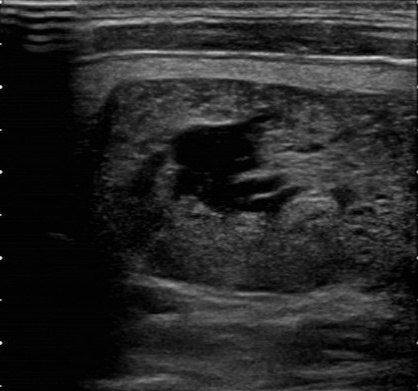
Still image from a thyroid ultrasound examination.
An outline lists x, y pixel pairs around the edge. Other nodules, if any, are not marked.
Benign nodule (needle biopsy): [104, 106, 95, 200, 108, 256, 131, 271, 211, 289, 296, 293, 386, 281, 418, 250, 413, 106, 401, 95, 167, 78, 122, 86].